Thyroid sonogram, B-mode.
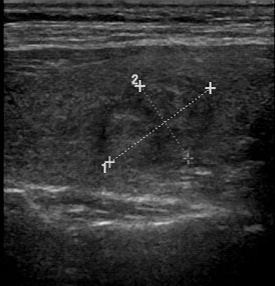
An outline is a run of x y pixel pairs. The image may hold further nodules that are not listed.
Biopsy-proven benign nodule at 210 83 195 77 169 77 132 84 120 91 109 102 102 129 103 148 109 162 125 167 154 169 187 160 204 143 211 126 214 93.